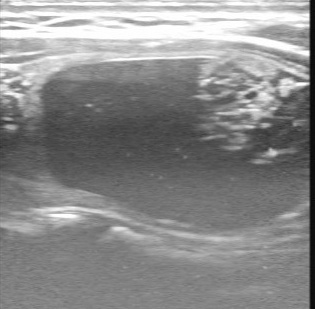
Thyroid sonogram, B-mode.
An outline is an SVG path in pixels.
Finding: There is a thyroid nodule at M43 80L45 168L86 191L201 233L259 232L299 216L310 199V83L285 71L223 54H157L57 66Z.
Biopsy outcome: benign.